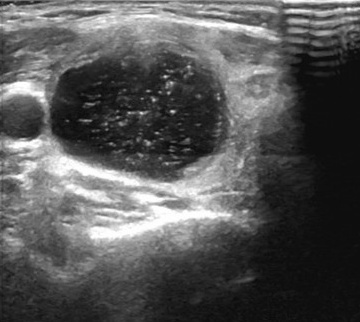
Grey-scale thyroid ultrasound image.
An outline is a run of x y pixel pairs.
Ultrasound: There is a thyroid nodule at 50 77 50 123 62 150 86 165 126 176 177 180 206 168 225 139 223 101 216 78 200 56 188 48 158 42 102 43 64 57.
Biopsy: benign.